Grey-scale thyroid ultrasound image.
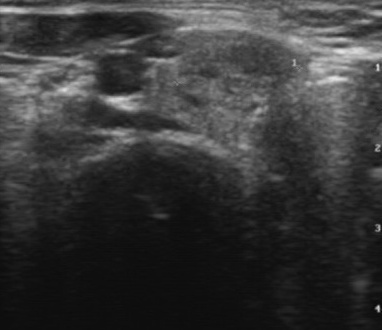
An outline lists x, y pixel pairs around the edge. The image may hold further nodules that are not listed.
Location: [178, 72, 180, 88, 186, 99, 217, 109, 248, 112, 266, 109, 295, 93, 302, 85, 304, 68, 294, 51, 276, 43, 257, 38, 224, 37, 201, 44, 185, 55]
Cytology: benign